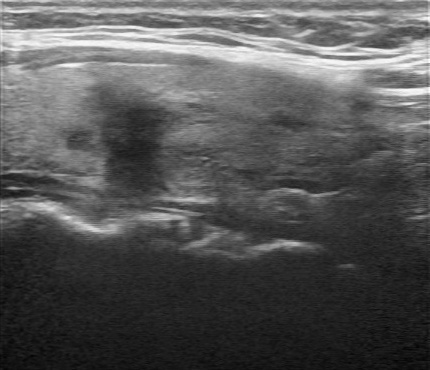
Thyroid sonogram, B-mode.
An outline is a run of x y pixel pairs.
The nodule is at 98 71 89 81 81 103 90 125 66 127 60 137 71 151 102 161 101 183 105 196 161 203 172 193 167 178 167 142 193 121 160 97 109 71. Needle biopsy: malignant.